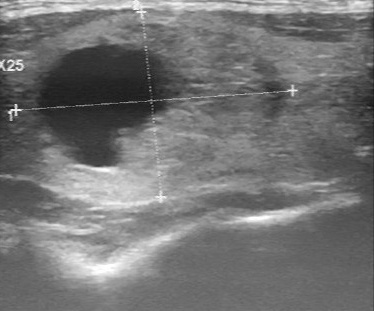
Thyroid sonogram, B-mode.
The image carries calipers.
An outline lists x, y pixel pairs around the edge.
Biopsy-proven benign nodule at [288, 85, 258, 49, 231, 30, 196, 17, 143, 11, 73, 26, 29, 49, 11, 72, 19, 145, 29, 167, 47, 182, 110, 198, 163, 193, 234, 169, 267, 138, 285, 107]. Its width is about three quarters of the image's.